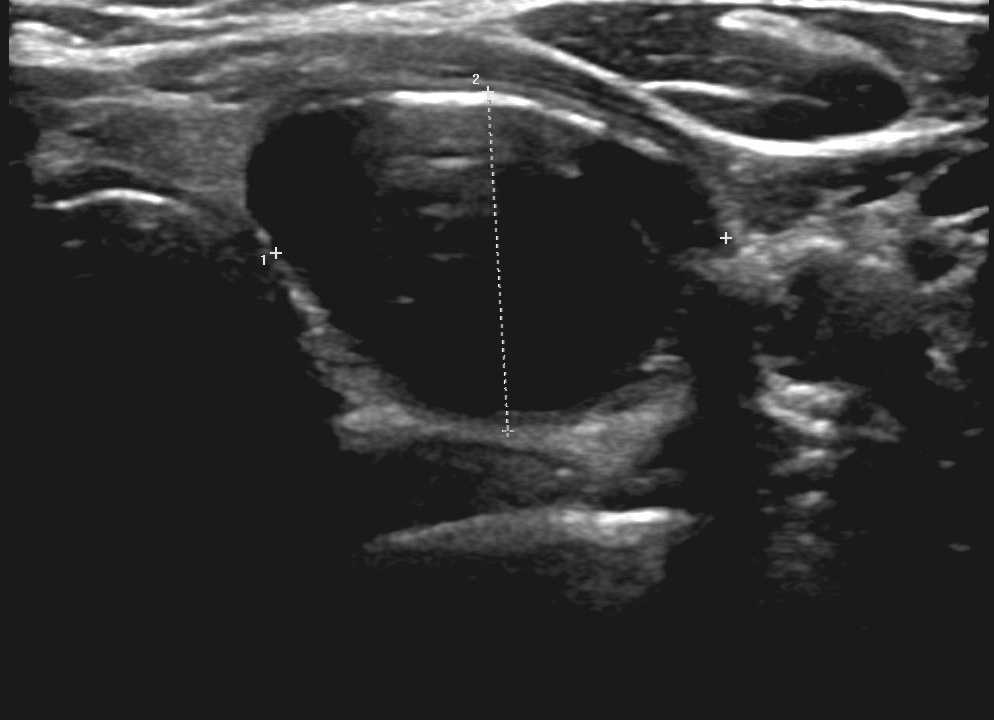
Still image from a thyroid ultrasound examination.
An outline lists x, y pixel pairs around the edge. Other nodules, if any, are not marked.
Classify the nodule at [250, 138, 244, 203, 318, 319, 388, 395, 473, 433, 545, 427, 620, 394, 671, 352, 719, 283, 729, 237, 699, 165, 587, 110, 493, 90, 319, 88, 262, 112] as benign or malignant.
It was benign on biopsy.